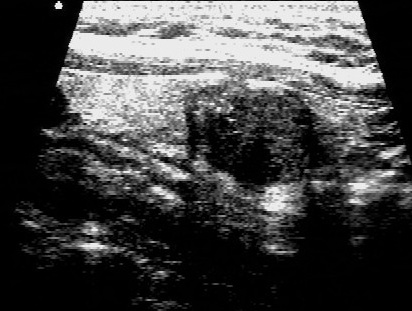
B-mode thyroid ultrasound.
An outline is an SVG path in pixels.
A nodule is marked at M183 100L186 126L183 173H191L200 161L209 163L238 184L244 196L267 194L271 186H293L307 180L315 164L318 141L313 109L303 96L284 87L257 86L224 77L192 90Z. Cytology from needle biopsy was malignant.